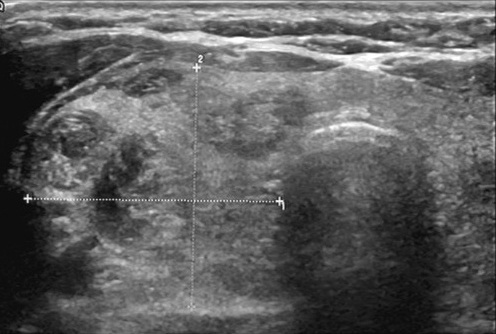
Still image from a thyroid ultrasound examination.
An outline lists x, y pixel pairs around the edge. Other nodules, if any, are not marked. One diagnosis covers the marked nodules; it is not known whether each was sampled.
{"nodules": [{"outline": [103, 115, 92, 111, 62, 112, 51, 119, 38, 142, 36, 187, 55, 192, 70, 191, 98, 166, 111, 132]}, {"outline": [121, 143, 101, 165, 91, 184, 90, 203, 98, 227, 108, 240, 128, 250, 160, 256, 185, 251, 197, 224, 186, 192, 175, 179, 163, 172, 157, 147, 141, 138]}, {"outline": [182, 76, 178, 70, 167, 65, 138, 65, 126, 68, 117, 73, 113, 78, 113, 84, 122, 94, 128, 97, 155, 97, 166, 93, 180, 85]}, {"outline": [305, 102, 294, 93, 282, 89, 263, 88, 243, 92, 204, 111, 199, 123, 199, 131, 205, 142, 218, 153, 236, 158, 266, 155, 291, 131, 302, 124, 307, 110]}], "recorded_diagnosis": "benign"}